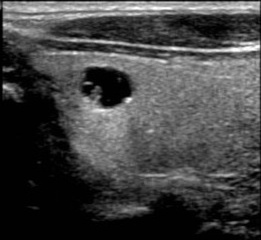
Thyroid sonogram, B-mode.
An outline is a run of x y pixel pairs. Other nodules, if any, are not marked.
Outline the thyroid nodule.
77 83 77 92 84 101 104 108 113 108 125 103 132 98 134 93 134 81 127 71 121 69 116 65 89 65 82 72
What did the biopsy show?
Benign.